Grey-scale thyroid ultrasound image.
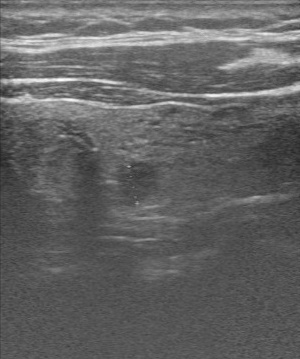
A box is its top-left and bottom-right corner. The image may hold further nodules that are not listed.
A focal thyroid nodule is seen at (114, 153), (162, 207). Cytology from needle biopsy was malignant.